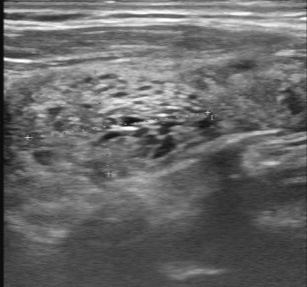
Still image from a thyroid ultrasound examination.
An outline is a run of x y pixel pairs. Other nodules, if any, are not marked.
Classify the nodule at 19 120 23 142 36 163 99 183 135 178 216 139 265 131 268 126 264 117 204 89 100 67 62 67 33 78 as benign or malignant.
Benign.